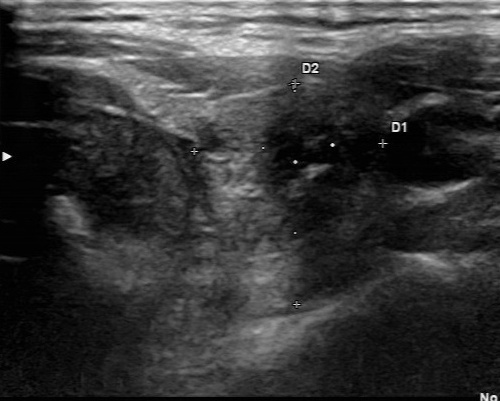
B-mode ultrasound of the thyroid.
The image carries calipers.
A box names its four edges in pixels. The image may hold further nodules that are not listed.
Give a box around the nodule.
left=179, top=77, right=394, bottom=256
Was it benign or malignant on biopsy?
Malignant.